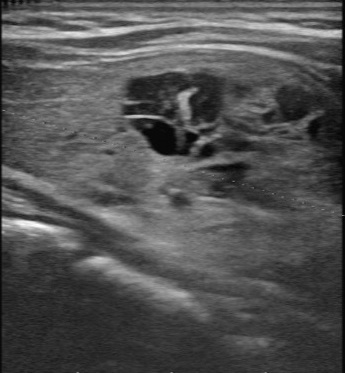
Grey-scale thyroid ultrasound image.
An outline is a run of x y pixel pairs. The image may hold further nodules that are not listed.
A nodule is marked at 123 88 119 98 123 137 138 168 157 186 184 196 267 207 319 205 334 195 341 173 342 115 334 95 321 85 290 73 206 73 143 78. Biopsy result: benign.